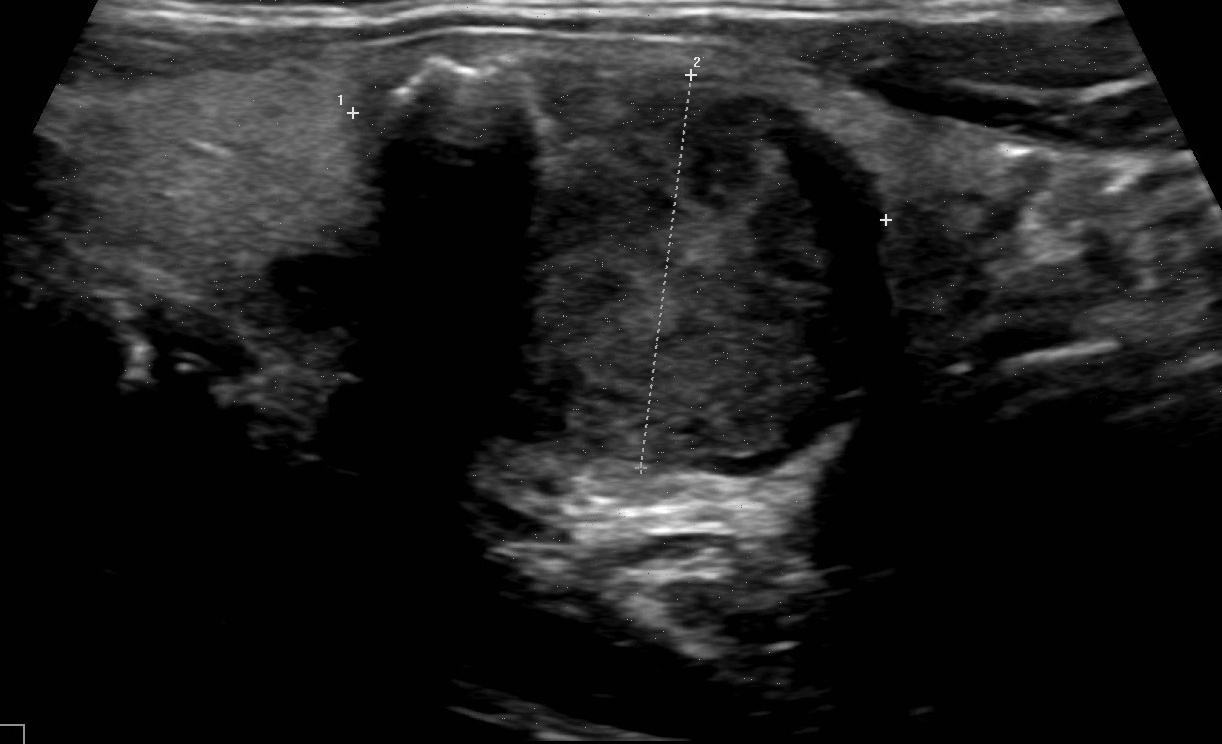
Thyroid sonogram, B-mode.
Calipers are visible.
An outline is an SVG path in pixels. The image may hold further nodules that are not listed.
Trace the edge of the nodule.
M674 79L541 153L536 314L560 355L544 442L716 478L784 472L850 412L888 334L899 242L866 166L768 90Z
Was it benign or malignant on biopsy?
Malignant.